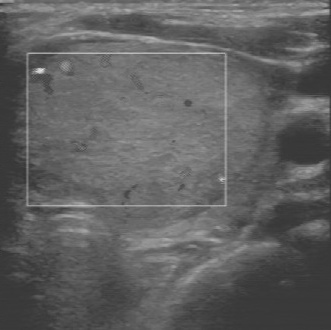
Thyroid ultrasound.
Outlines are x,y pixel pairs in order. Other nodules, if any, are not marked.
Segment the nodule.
[2,91,17,175,36,188,90,195,112,209,118,224,178,223,220,195,253,158,270,118,259,75,234,59,152,38,79,38,31,54]
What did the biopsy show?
Benign on needle biopsy.